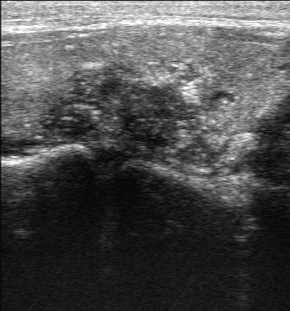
B-mode thyroid ultrasound.
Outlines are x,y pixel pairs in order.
A focal thyroid nodule is seen at [37,117,37,129,50,141,67,136,209,176,235,163,230,150,238,129,234,113,240,102,206,82,199,70,157,61,88,63,61,77]. Needle biopsy: benign.